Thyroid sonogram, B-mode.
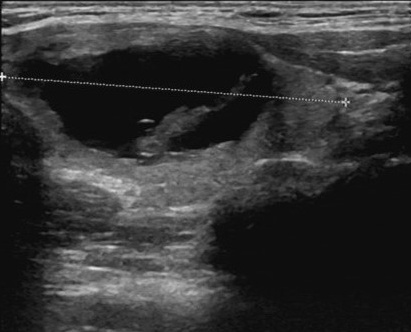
The image carries calipers.
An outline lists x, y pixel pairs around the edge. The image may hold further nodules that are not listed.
Benign nodule (needle biopsy): [9, 70, 12, 90, 49, 131, 132, 165, 185, 161, 244, 140, 268, 113, 277, 84, 274, 67, 251, 39, 175, 29, 37, 39].